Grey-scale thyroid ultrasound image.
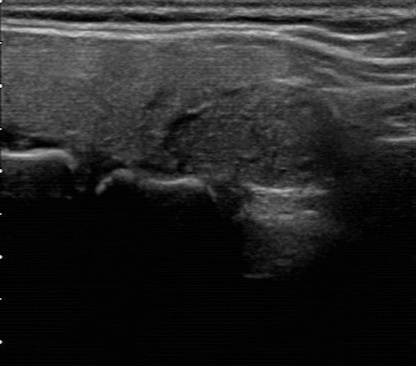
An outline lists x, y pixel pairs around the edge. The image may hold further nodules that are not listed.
Nodule: [339, 130, 328, 107, 311, 92, 289, 86, 267, 86, 211, 101, 191, 111, 170, 128, 167, 147, 174, 163, 198, 178, 249, 186, 309, 185, 332, 169, 338, 154]
Biopsy result: benign